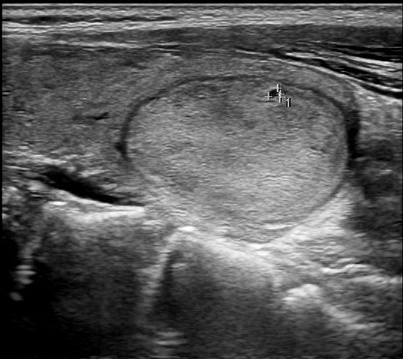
Thyroid sonogram, B-mode.
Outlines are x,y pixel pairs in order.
A focal thyroid nodule is seen at [131,104,117,138,123,157,164,194,239,224,278,227,304,220,328,207,353,170,354,130,336,97,306,83,263,76,196,79,151,90]. Cytology from needle biopsy was benign.